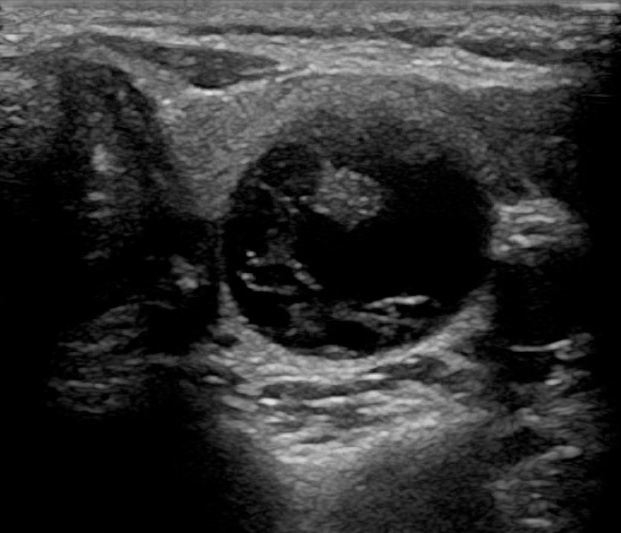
Grey-scale thyroid ultrasound image.
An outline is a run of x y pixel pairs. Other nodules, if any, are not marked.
A focal thyroid nodule is seen at 443 112 318 103 259 138 224 184 210 241 237 325 276 349 356 367 411 348 482 298 509 179 493 144. Its width is about half of the image's. Benign on needle biopsy.